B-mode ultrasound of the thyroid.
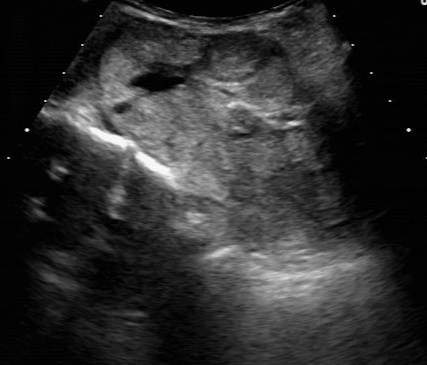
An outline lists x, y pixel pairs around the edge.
Benign nodule (needle biopsy): [107, 29, 93, 81, 111, 135, 123, 136, 181, 179, 185, 192, 228, 209, 298, 211, 326, 228, 349, 220, 318, 168, 319, 149, 308, 126, 327, 92, 297, 75, 290, 49, 255, 26, 202, 31, 129, 17]. It spans about three fifths of the image width.